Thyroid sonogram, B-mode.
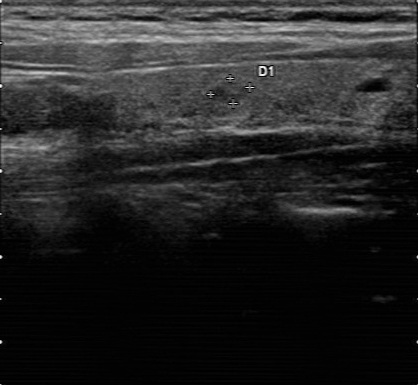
Calipers have been placed.
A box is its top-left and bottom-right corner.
nodule: (209, 76), (251, 107)
diagnosis: benign